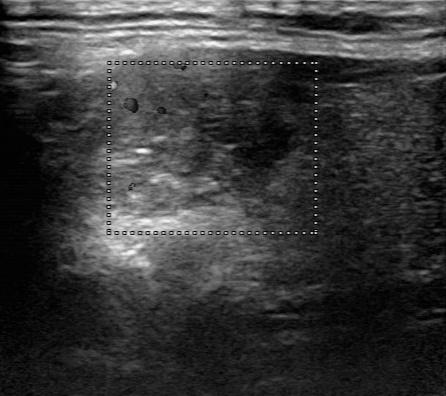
Ultrasound image of the thyroid gland.
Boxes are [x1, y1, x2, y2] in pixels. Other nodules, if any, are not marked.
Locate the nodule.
[34, 67, 318, 245]
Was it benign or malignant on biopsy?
Malignant.